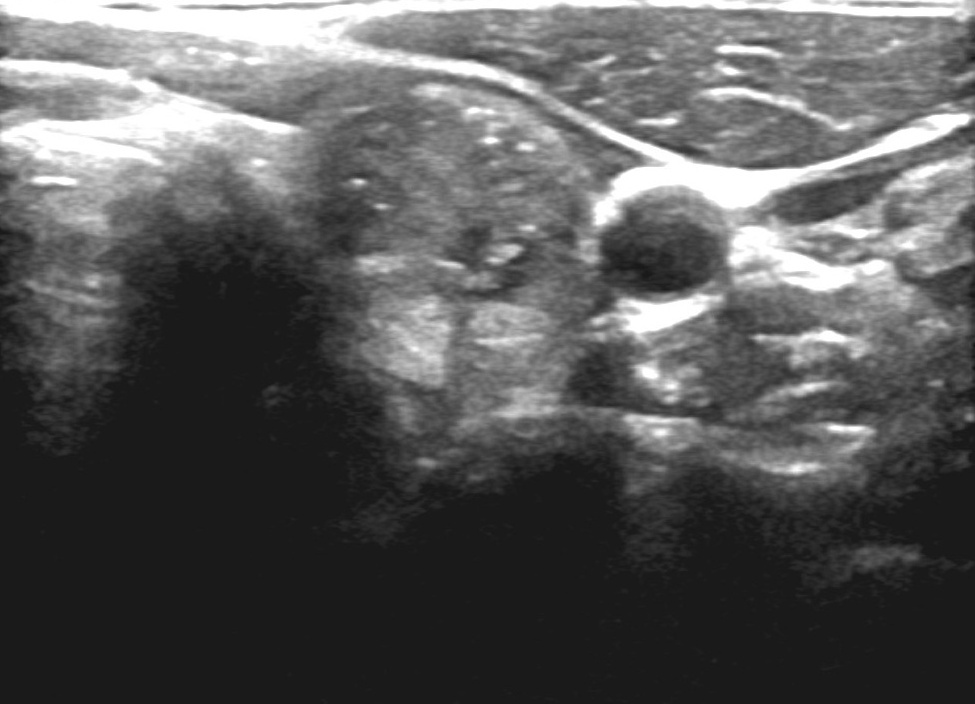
B-mode ultrasound of the thyroid.
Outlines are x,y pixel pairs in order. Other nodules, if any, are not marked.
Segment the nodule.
[349,106,320,145,318,181,326,236,351,259,438,293,494,298,530,281,562,246,589,189,580,153,538,110,495,94,431,87,388,92]
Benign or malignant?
Malignant.